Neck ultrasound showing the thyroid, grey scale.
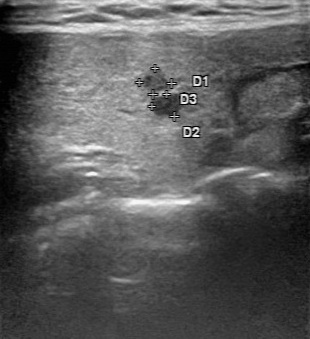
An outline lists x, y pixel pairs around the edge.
Finding: The nodule is at [150, 64, 138, 74, 137, 80, 148, 101, 148, 106, 151, 114, 159, 120, 176, 120, 180, 117, 188, 102, 187, 80, 184, 77, 165, 75, 161, 69, 156, 65, 156, 63].
Biopsy outcome: malignant.